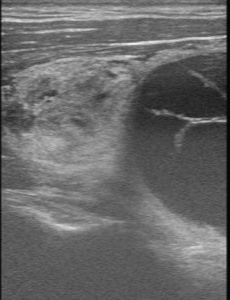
B-mode ultrasound of the thyroid.
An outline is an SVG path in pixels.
Thyroid nodule: M224 60L203 46L28 64L5 84L11 163L39 189L131 202L220 236L227 203Z. Cytology from needle biopsy was benign.